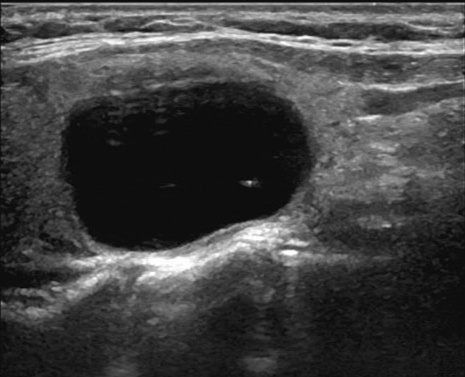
B-mode thyroid ultrasound.
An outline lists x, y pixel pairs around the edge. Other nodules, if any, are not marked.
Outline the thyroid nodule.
[293, 93, 247, 68, 137, 70, 90, 88, 67, 108, 58, 125, 58, 173, 83, 239, 134, 254, 203, 251, 283, 213, 311, 181, 320, 144]
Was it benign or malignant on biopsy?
Biopsy result: benign.